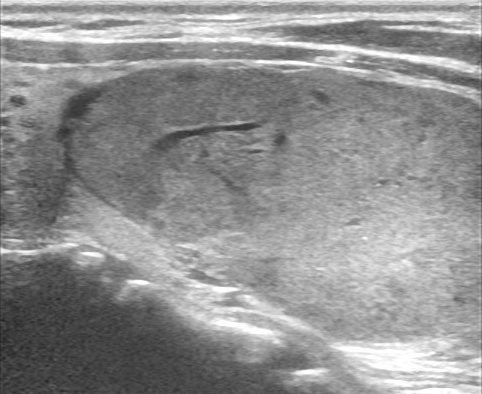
B-mode ultrasound of the thyroid.
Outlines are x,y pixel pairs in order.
The nodule is at [61,101,51,143,64,175,132,232,209,320,394,361,482,362,482,103,350,70,242,59,115,73]. It was malignant on biopsy.